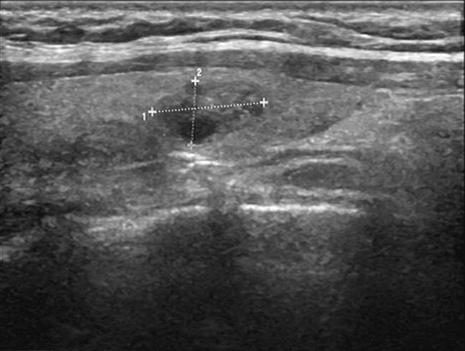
Still image from a thyroid ultrasound examination.
Calipers are visible.
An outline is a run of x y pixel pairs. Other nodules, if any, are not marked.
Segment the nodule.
151 111 159 129 167 138 184 145 224 139 247 128 265 114 268 106 262 95 246 84 194 82 168 91 155 100
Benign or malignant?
It was benign on biopsy.